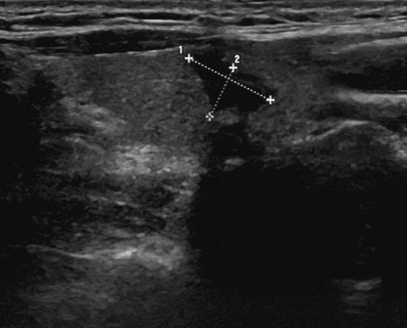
Thyroid sonogram, B-mode.
The image carries calipers.
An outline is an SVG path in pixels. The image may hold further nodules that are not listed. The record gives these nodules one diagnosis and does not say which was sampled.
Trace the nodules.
One lobed outline is marked, which may hold touching nodules: M185 41L182 62L187 71L198 78L203 96L204 119L193 126L187 142L204 173L238 174L260 170L268 133L256 126L255 115L269 109L277 92L257 75L223 60L229 47L222 43Z.
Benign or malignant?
The diagnosis recorded for this image is malignant.